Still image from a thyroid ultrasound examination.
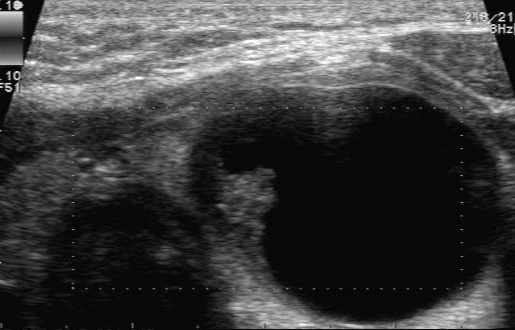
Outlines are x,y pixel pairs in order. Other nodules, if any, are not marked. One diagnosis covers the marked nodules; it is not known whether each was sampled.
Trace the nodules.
There are two marked nodules (left to right): [61,195,50,214,41,258,57,308,95,327,179,325,207,308,207,276,196,233,177,201,153,182,116,177,82,184]; [208,96,183,142,186,187,207,230,308,319,348,329,415,324,463,304,497,269,515,208,511,168,493,139,439,99,372,90].
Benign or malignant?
The diagnosis recorded for this image is benign.